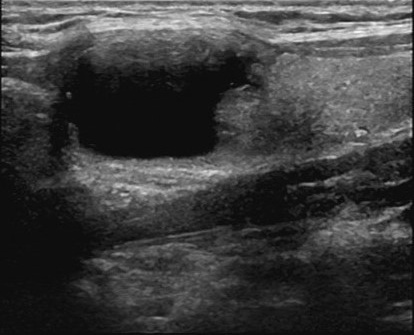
Still image from a thyroid ultrasound examination.
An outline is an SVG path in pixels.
Nodule: M280 53L267 44L221 39L190 27L111 29L78 37L47 52L43 64L57 96L49 111L48 158L81 152L107 161H184L236 149L243 135L218 120L224 100L270 103Z
Biopsy result: benign